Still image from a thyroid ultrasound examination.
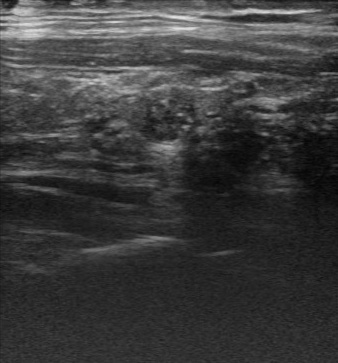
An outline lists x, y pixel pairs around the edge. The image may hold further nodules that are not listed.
{"nodules": [{"outline": [193, 93, 184, 91, 175, 85, 169, 89, 155, 90, 139, 95, 130, 115, 130, 129, 144, 141, 170, 146, 179, 146, 190, 137, 197, 122, 198, 109]}], "biopsy": "malignant"}